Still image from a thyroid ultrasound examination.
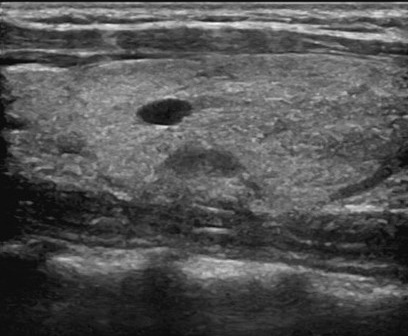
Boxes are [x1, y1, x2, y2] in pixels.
nodule: [134, 96, 193, 127]
biopsy: benign